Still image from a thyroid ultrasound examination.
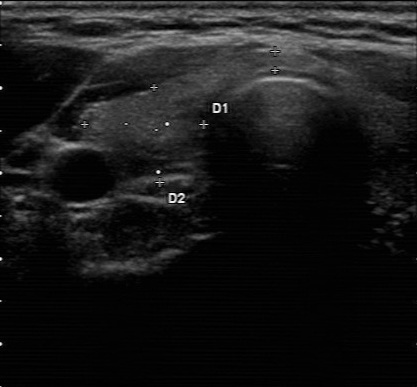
The image carries calipers.
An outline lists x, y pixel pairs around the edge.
nodule: [180, 97, 174, 109, 176, 116, 180, 121, 190, 126, 199, 125, 205, 118, 206, 104, 190, 96]
diagnosis: benign